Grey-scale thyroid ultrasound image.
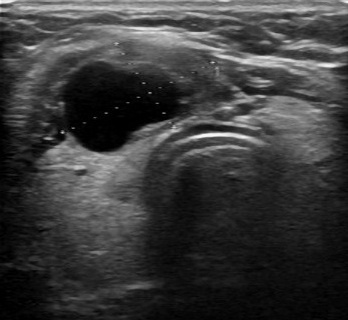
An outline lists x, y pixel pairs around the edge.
Findings: A focal thyroid nodule is seen at [24, 150, 32, 160, 63, 146, 116, 154, 198, 120, 225, 124, 238, 116, 269, 115, 274, 96, 320, 102, 338, 94, 308, 75, 236, 61, 207, 47, 137, 38, 53, 51, 31, 73, 21, 124].
Cytology: benign.